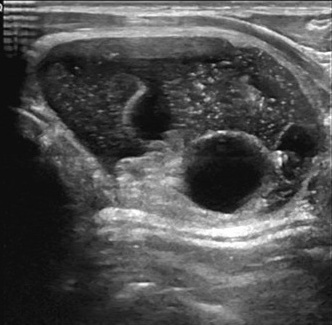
Neck ultrasound showing the thyroid, grey scale.
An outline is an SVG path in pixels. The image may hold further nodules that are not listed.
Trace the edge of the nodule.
M31 60L35 97L90 164L103 200L117 209L213 227L259 223L301 196L327 142V121L306 85L275 53L253 42L216 34L68 39Z
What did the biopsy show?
Benign.